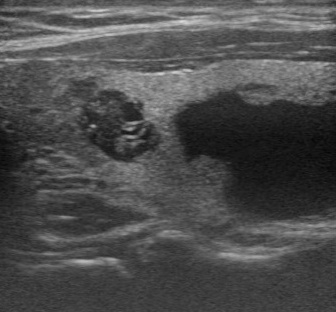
B-mode thyroid ultrasound.
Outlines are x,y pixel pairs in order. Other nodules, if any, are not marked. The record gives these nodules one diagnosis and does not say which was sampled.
Ultrasound: Two nodules are marked, from left to right: [92,91,84,99,81,110,83,132,91,144,108,156,126,160,140,159,149,153,153,141,152,121,140,101,127,91,118,87]; [178,106,172,123,184,173,197,192,226,211,269,222,336,222,336,88,235,82].
Diagnosis: benign, recorded for the image as a whole.